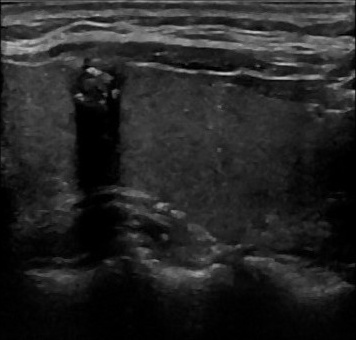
B-mode thyroid ultrasound.
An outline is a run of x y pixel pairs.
A nodule is marked at 86 56 72 68 69 74 69 82 67 88 71 97 81 104 93 109 107 109 108 103 110 101 119 98 126 80 123 70 124 61 101 55. It spans about a sixth of the image width. Needle biopsy: malignant.